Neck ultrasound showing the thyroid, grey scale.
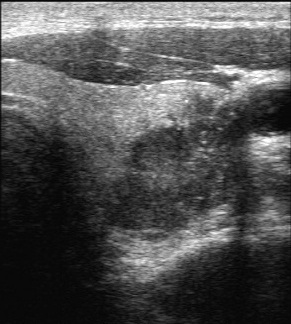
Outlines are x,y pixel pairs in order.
A nodule is marked at [234,94,191,91,182,109,170,113,158,126,125,139,116,167,93,198,92,215,143,244,220,233,249,235,260,219,263,189,250,151,244,107]. It spans about three fifths of the image width. Malignant on needle biopsy.